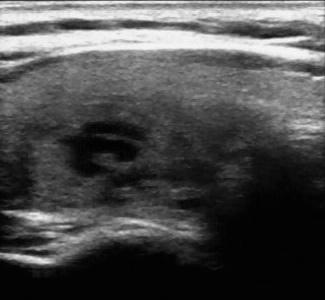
B-mode thyroid ultrasound.
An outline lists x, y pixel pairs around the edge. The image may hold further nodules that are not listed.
{"nodules": [{"outline": [62, 147, 66, 151, 66, 166, 82, 174, 94, 176, 114, 172, 127, 166, 145, 144, 147, 134, 144, 126, 138, 122, 103, 122, 91, 120, 74, 127, 65, 134]}], "biopsy": "benign"}